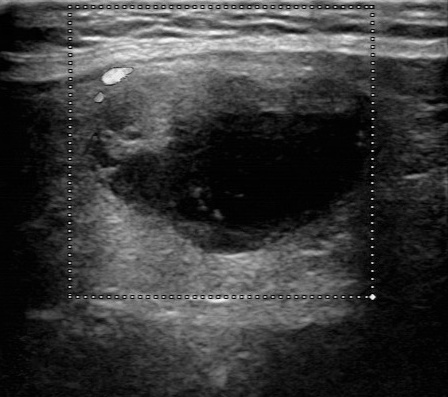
Ultrasound image of the thyroid gland.
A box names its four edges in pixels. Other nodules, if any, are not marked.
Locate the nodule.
left=79, top=58, right=404, bottom=253
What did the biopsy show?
Needle biopsy: benign.